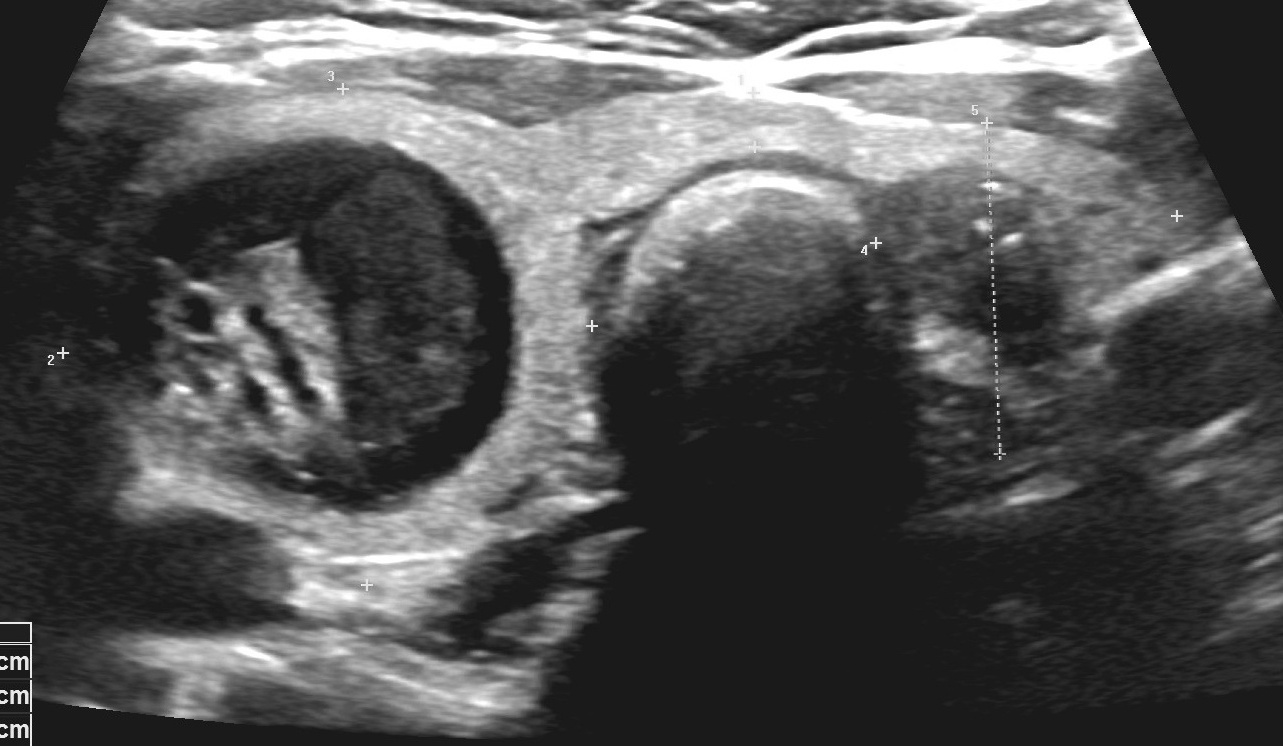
B-mode ultrasound of the thyroid.
Calipers have been placed.
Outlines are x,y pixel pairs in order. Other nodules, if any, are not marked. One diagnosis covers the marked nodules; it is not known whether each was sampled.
There are two marked nodules (left to right): [373,132,303,138,191,173,132,220,109,256,102,298,107,352,162,445,327,516,428,498,482,452,519,401,514,268,495,222,463,181]; [874,179,868,197,888,263,939,320,960,331,1003,338,1032,336,1053,323,1064,272,1064,233,1052,201,1018,178,963,155]. The diagnosis recorded for this image is malignant.